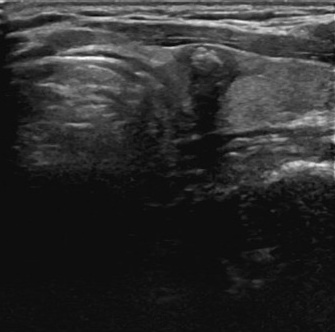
Still image from a thyroid ultrasound examination.
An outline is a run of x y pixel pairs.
The nodule is at 173 54 174 60 184 72 184 84 196 91 222 95 238 80 242 71 235 53 208 43 189 43 181 47. Biopsy result: malignant.